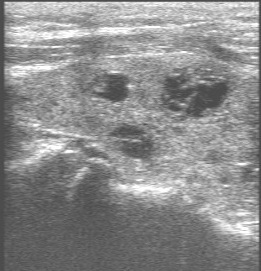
Neck ultrasound showing the thyroid, grey scale.
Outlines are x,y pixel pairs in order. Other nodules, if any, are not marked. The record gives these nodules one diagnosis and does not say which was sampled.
Ultrasound: Three nodules are marked, from left to right: [125,69,113,66,96,68,87,80,86,91,90,99,105,103,120,101,125,92,127,83]; [113,125,109,131,110,137,121,150,132,155,146,154,151,146,149,133,125,123]; [167,74,165,82,165,98,172,111,188,118,208,117,218,109,226,97,226,82,215,72,203,69,177,67].
Diagnosis: benign, recorded for the image as a whole.